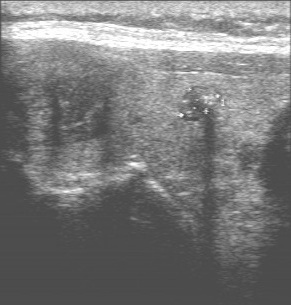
Grey-scale thyroid ultrasound image.
The image carries calipers.
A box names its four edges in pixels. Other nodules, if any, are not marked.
A nodule is marked at left=175, top=82, right=232, bottom=127. Biopsy result: malignant.